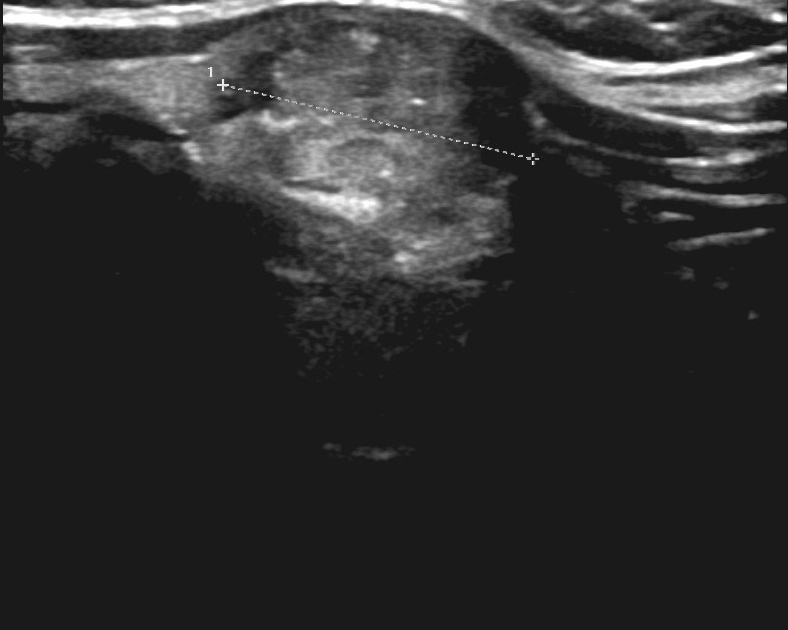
B-mode ultrasound of the thyroid.
Calipers are visible.
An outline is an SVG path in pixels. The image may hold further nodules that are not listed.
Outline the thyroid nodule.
M216 83L218 117L251 170L291 201L368 227L427 229L492 212L523 179L535 148L506 80L459 47L398 32L297 28L254 45Z
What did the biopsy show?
Malignant.